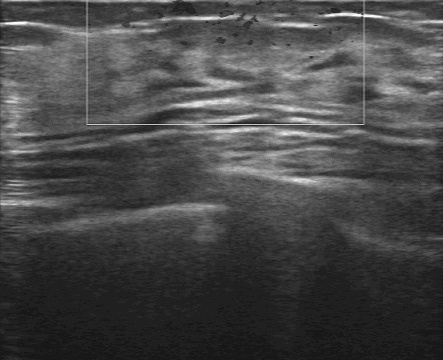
Still image from a thyroid ultrasound examination.
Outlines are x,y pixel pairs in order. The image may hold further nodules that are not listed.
A thyroid nodule, benign on biopsy, at [124,78,226,78,263,72,298,46,340,35,304,24,270,29,214,20,164,22,128,35].